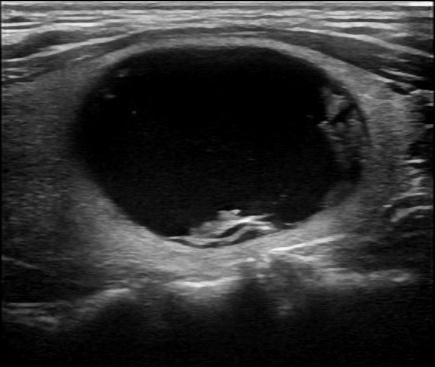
Thyroid sonogram, B-mode.
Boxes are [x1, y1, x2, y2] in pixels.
A nodule is marked at [63, 44, 371, 248]. Needle biopsy: benign.